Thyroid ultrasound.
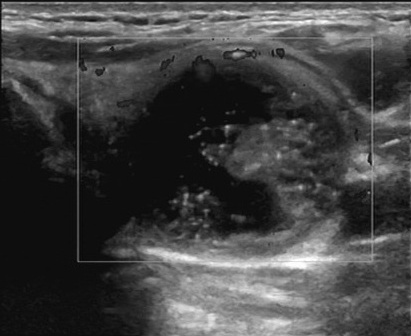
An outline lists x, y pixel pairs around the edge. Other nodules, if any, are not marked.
{"nodules": [{"outline": [170, 70, 113, 127, 98, 161, 110, 209, 124, 226, 167, 249, 237, 258, 287, 247, 329, 218, 356, 170, 354, 137, 341, 111, 306, 87, 252, 63, 219, 59]}], "biopsy": "benign"}